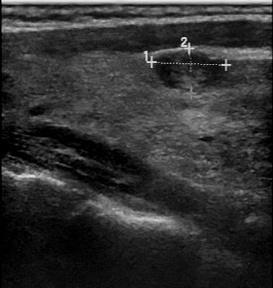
B-mode ultrasound of the thyroid.
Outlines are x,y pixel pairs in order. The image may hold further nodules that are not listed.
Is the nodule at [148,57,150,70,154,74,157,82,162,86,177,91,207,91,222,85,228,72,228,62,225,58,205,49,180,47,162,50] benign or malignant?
Cytology from needle biopsy was benign.